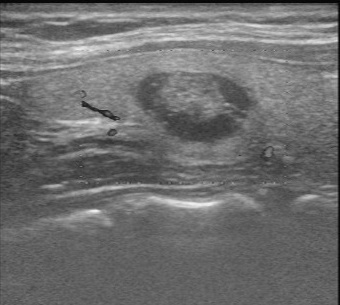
B-mode thyroid ultrasound.
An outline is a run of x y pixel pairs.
Finding: A nodule is marked at 139 86 143 99 154 119 177 134 194 138 219 139 241 127 251 107 252 93 222 76 197 72 156 72 142 75. It spans about a third of the image width.
Biopsy outcome: benign.